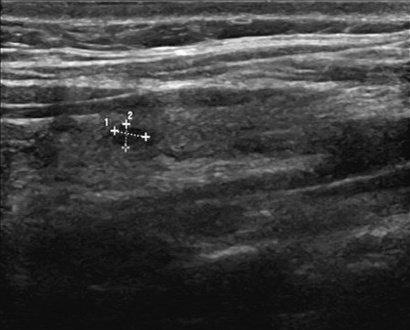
Grey-scale thyroid ultrasound image.
The image carries calipers.
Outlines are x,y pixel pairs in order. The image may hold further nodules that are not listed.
A nodule is marked at [111,127,111,135,119,143,125,146,145,146,153,134,148,126,134,122,119,122,112,125]. The diagnosis on record is benign.